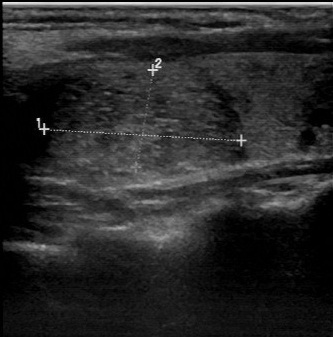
Neck ultrasound showing the thyroid, grey scale.
The image carries calipers.
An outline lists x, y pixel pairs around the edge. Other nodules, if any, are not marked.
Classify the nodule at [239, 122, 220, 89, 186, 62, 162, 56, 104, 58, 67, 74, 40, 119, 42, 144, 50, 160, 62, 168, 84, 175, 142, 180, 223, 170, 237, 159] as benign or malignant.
Benign on needle biopsy.